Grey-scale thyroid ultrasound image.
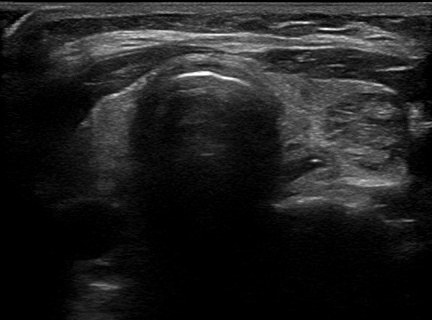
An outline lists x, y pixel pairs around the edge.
Ultrasound: A focal thyroid nodule is seen at [328, 112, 328, 135, 353, 169, 380, 170, 398, 164, 410, 147, 409, 113, 399, 99, 376, 94, 349, 95, 339, 101].
Biopsy: benign.